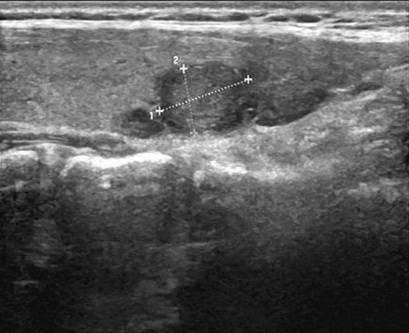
Still image from a thyroid ultrasound examination.
The image carries calipers.
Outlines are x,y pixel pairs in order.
The nodule is at [106,130,126,142,288,129,339,96,359,101,389,87,391,74,409,62,407,47,237,31,231,35,231,42,240,44,231,49,232,60,178,60,159,67,148,81,149,100,109,116]. Biopsy result: malignant.